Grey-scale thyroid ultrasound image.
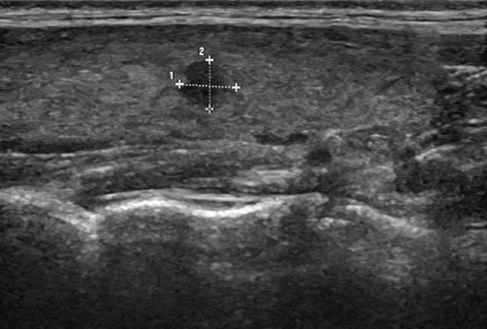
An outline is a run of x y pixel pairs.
Finding: A nodule is marked at 195 59 176 71 185 81 173 86 175 91 183 98 186 104 192 105 208 115 228 105 240 83 237 76 230 74 219 63 211 59. It spans about an eighth of the image width.
Biopsy outcome: malignant.